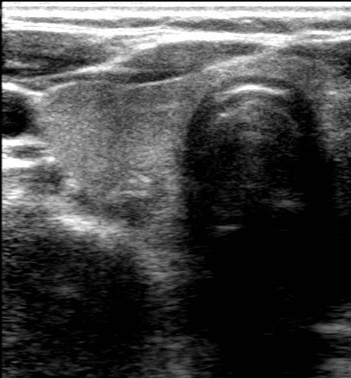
Grey-scale thyroid ultrasound image.
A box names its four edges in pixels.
A thyroid nodule, benign on biopsy, at left=68, top=169, right=166, bottom=234.